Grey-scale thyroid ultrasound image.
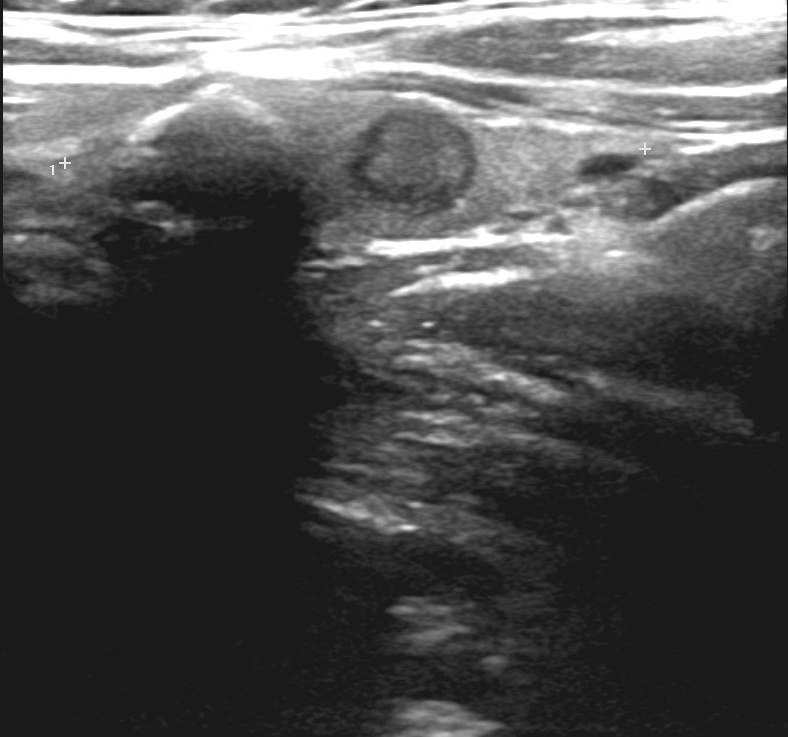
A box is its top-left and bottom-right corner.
Biopsy-proven malignant nodule at (357, 107), (472, 215).